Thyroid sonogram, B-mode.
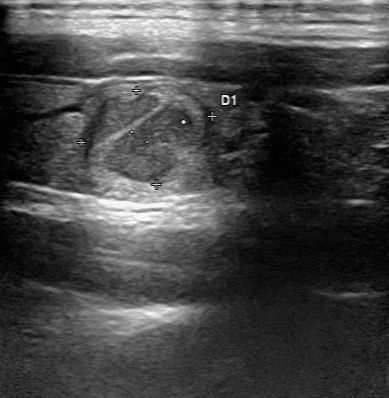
The image carries calipers.
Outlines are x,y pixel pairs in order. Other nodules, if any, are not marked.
Benign nodule (needle biopsy): [102,89,82,130,82,166,93,175,156,183,179,170,206,140,209,116,204,105,192,92,176,83,122,81].